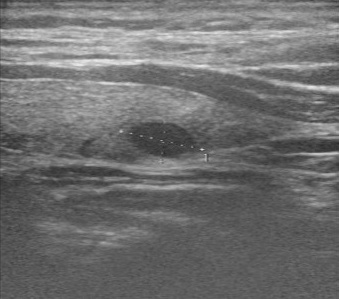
Thyroid sonogram, B-mode.
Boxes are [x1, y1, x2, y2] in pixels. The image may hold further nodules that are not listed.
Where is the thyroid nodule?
[123, 120, 198, 158]
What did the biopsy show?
It was benign on biopsy.